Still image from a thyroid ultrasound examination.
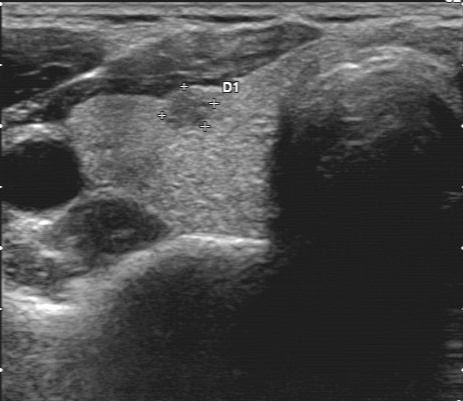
The image carries calipers.
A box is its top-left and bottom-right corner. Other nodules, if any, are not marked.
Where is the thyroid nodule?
(161, 85), (215, 134)
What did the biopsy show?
Malignant.